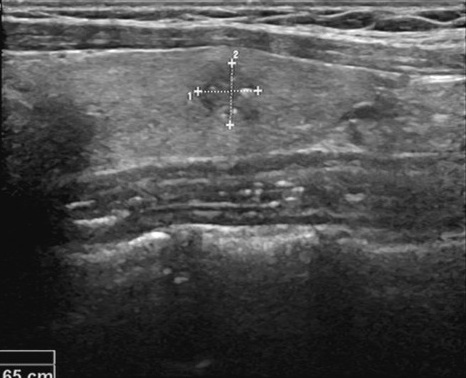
Thyroid sonogram, B-mode.
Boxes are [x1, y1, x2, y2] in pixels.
The nodule is at [196, 62, 259, 126]. Needle biopsy: benign.